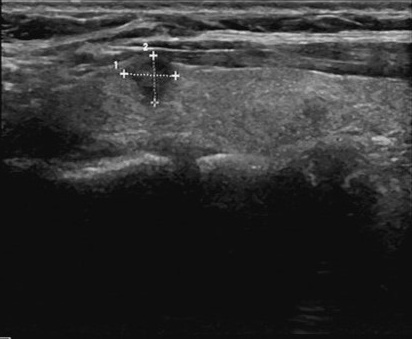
Thyroid sonogram, B-mode.
Calipers are visible.
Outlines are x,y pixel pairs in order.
A focal thyroid nodule is seen at [149,55,133,62,127,67,125,72,135,83,148,100,157,103,169,94,171,86,178,72,174,66,166,60]. It was malignant on biopsy.